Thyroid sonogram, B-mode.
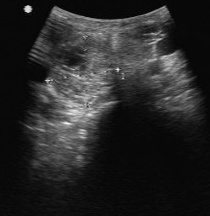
Calipers are visible.
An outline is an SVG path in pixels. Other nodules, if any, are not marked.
Nodule: M63 37L54 49L50 67L49 81L54 91L61 98L79 104H100L109 101L120 85V67L116 55L103 40L94 35L69 34Z
Biopsy result: benign